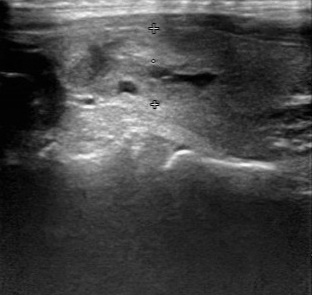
Thyroid sonogram, B-mode.
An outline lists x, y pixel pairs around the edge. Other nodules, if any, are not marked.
Ultrasound: There is a thyroid nodule at [66, 93, 74, 103, 84, 107, 93, 104, 165, 107, 200, 97, 218, 83, 221, 70, 159, 37, 132, 31, 85, 45, 67, 68].
Biopsy: benign.